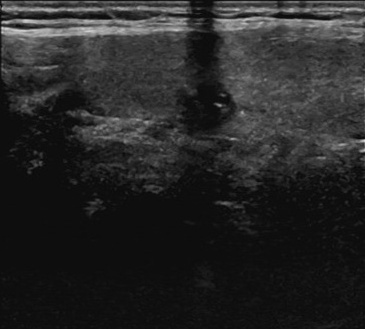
Grey-scale thyroid ultrasound image.
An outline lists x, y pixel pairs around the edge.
A nodule is marked at [234, 91, 228, 86, 217, 83, 197, 88, 178, 85, 174, 91, 172, 99, 173, 123, 176, 132, 190, 136, 206, 137, 223, 130, 236, 118, 240, 110]. Biopsy result: malignant.